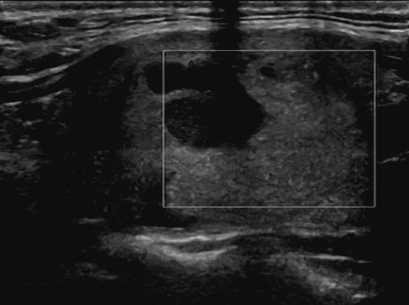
Still image from a thyroid ultrasound examination.
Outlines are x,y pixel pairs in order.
Finding: A focal thyroid nodule is seen at [143,69,148,109,158,133,169,143,201,151,226,151,269,143,287,131,303,113,308,92,302,80,285,67,240,57,178,54,152,60]. Its width is about two fifths of the image's.
Biopsy outcome: benign.